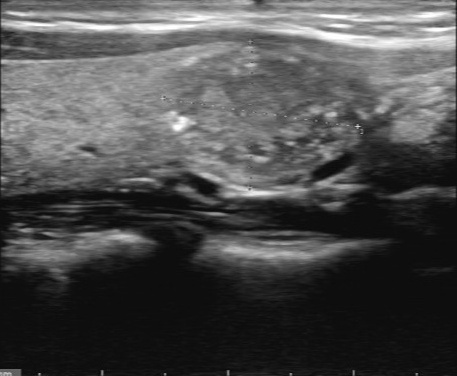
Grey-scale thyroid ultrasound image.
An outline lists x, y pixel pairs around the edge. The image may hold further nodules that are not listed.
{"nodules": [{"outline": [162, 80, 158, 98, 164, 128, 181, 154, 216, 179, 256, 192, 310, 190, 358, 166, 370, 150, 380, 116, 393, 101, 369, 71, 316, 59, 289, 42, 240, 41, 193, 54, 173, 65]}], "biopsy": "malignant"}